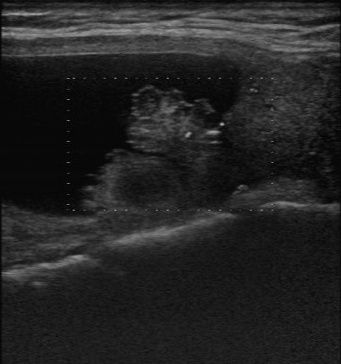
Still image from a thyroid ultrasound examination.
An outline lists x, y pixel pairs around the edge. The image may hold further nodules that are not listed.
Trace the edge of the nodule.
[245, 66, 230, 54, 174, 42, 33, 51, 14, 60, 4, 118, 4, 207, 29, 218, 100, 220, 210, 191, 237, 160, 248, 104]
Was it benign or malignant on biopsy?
Cytology from needle biopsy was benign.